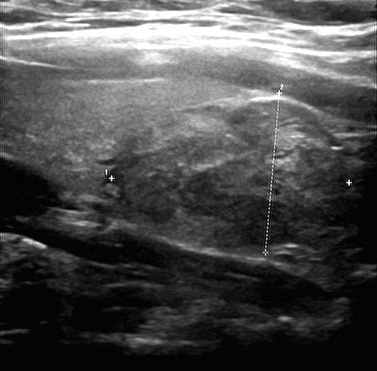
Neck ultrasound showing the thyroid, grey scale.
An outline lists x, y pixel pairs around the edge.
Findings: Thyroid nodule: [349, 147, 332, 124, 288, 98, 196, 103, 136, 127, 110, 160, 115, 201, 140, 226, 226, 252, 310, 265, 332, 259, 350, 232, 355, 185].
Cytology: benign.